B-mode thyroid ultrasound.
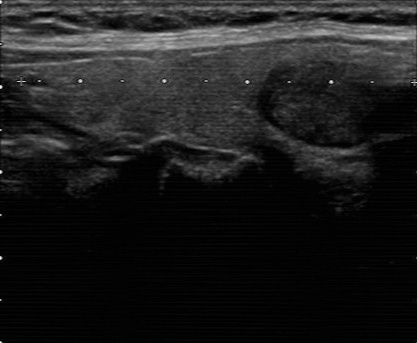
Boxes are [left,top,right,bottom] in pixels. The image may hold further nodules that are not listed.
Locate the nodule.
[256,58,396,149]
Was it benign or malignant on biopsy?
Malignant on needle biopsy.